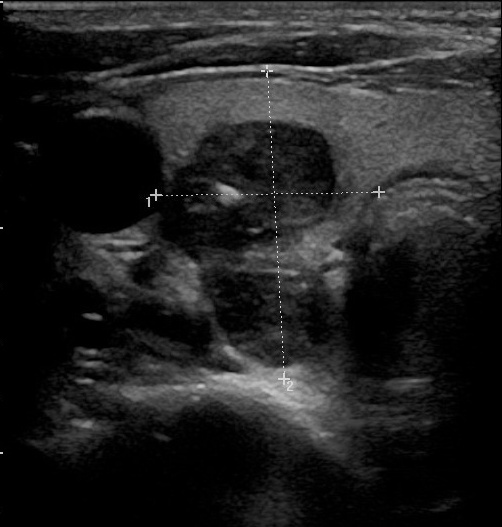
Thyroid sonogram, B-mode.
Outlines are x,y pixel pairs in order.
Findings: A nodule is marked at [154,223,157,241,187,258,238,256,270,244,299,240,334,221,341,177,306,122,218,116,196,142,193,155,175,165].
Cytology: benign.